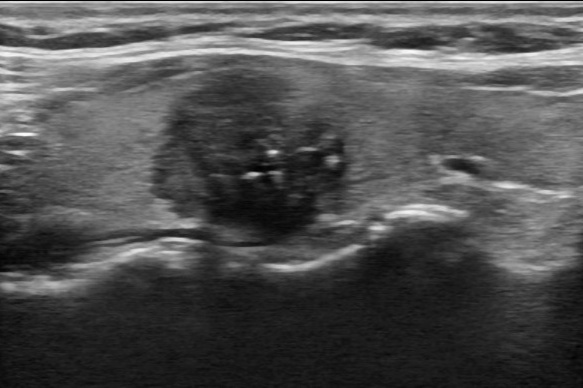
Thyroid sonogram, B-mode.
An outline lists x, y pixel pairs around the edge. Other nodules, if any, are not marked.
Finding: A focal thyroid nodule is seen at [204, 74, 185, 90, 162, 124, 147, 189, 153, 198, 162, 201, 169, 214, 269, 240, 289, 241, 331, 216, 348, 188, 352, 146, 335, 115, 308, 92, 265, 71].
Biopsy outcome: malignant.